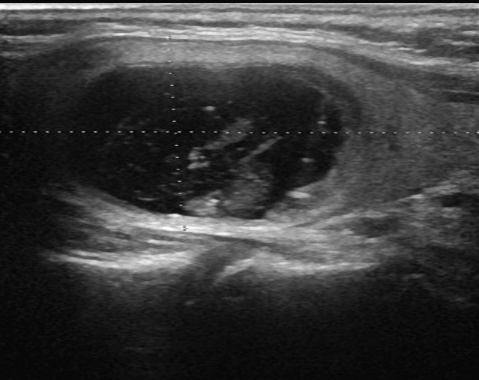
Thyroid sonogram, B-mode.
Calipers have been placed.
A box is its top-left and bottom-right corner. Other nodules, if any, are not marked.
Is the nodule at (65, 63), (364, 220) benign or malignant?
Biopsy result: benign.